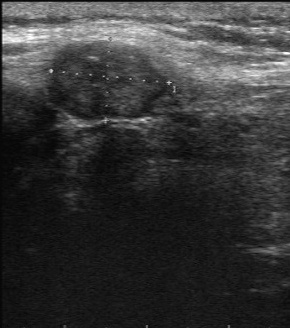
B-mode ultrasound of the thyroid.
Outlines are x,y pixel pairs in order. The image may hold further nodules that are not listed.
Finding: A nodule is marked at [48,55,43,83,49,102,73,120,106,123,146,118,168,111,177,104,181,95,179,77,174,69,148,50,126,41,95,35,69,39,53,46].
Biopsy outcome: malignant.